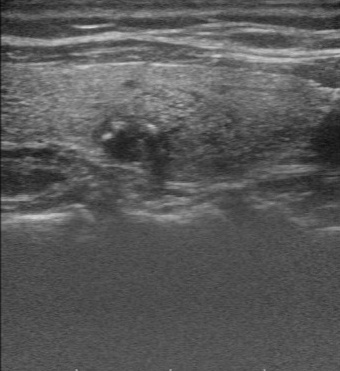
Thyroid sonogram, B-mode.
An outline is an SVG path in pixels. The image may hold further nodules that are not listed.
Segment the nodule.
M95 135L108 154L123 161H151L160 171L171 154L164 132L150 117L127 116L111 118Z
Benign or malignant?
Malignant.